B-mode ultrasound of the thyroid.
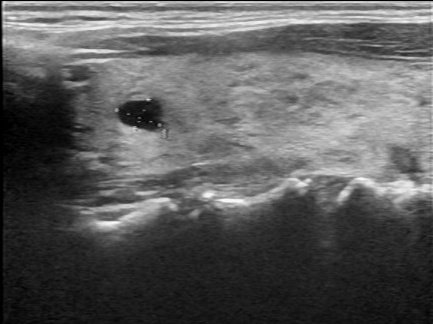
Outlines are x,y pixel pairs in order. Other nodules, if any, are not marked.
A nodule is marked at [115,108,114,117,118,124,135,127,147,132,156,133,170,140,172,126,168,123,167,113,158,97,155,96,142,100,129,98,121,101]. Biopsy result: benign.